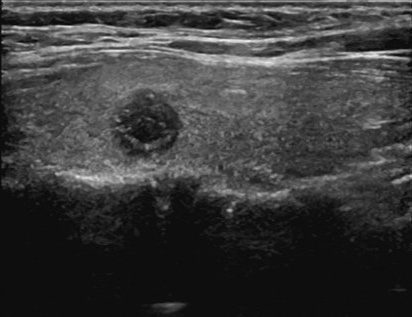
Thyroid sonogram, B-mode.
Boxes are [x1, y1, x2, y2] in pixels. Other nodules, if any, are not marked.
{"nodules": [{"box": [108, 91, 181, 158]}], "biopsy": "malignant"}